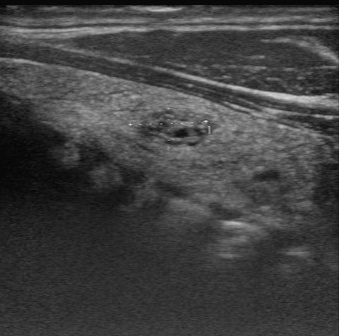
B-mode thyroid ultrasound.
Calipers are visible.
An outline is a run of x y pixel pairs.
Finding: There is a thyroid nodule at 132 124 140 136 167 149 198 147 213 135 212 118 204 114 185 110 155 109 136 114.
Biopsy outcome: benign.